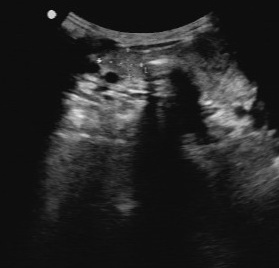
Grey-scale thyroid ultrasound image.
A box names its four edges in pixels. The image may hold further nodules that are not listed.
Ultrasound: There is a thyroid nodule at left=94, top=48, right=149, bottom=79.
Biopsy: benign.